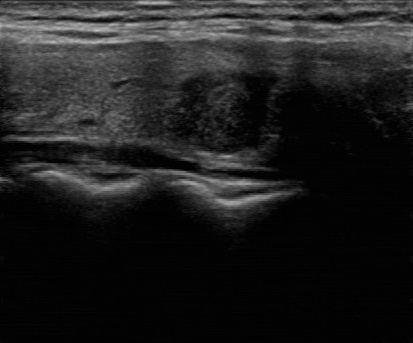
Grey-scale thyroid ultrasound image.
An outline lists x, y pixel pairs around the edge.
A thyroid nodule, malignant on biopsy, at [181, 80, 173, 102, 165, 110, 163, 123, 166, 131, 180, 142, 214, 154, 237, 156, 245, 152, 260, 151, 270, 122, 268, 98, 282, 77, 260, 67, 209, 67].